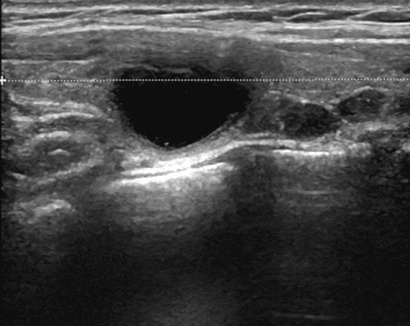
Grey-scale thyroid ultrasound image.
The image carries calipers.
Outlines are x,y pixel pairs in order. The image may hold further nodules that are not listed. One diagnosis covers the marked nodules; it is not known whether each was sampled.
Two nodules are marked, from left to right: [113,87,113,100,131,132,148,145,164,149,189,148,203,142,233,122,250,102,250,87,243,77,208,63,187,60,137,59,123,66]; [392,103,387,94,376,89,362,90,322,103,283,101,274,108,270,127,277,137,298,141,309,140,340,128,381,120,389,113]. The diagnosis recorded for this image is benign.